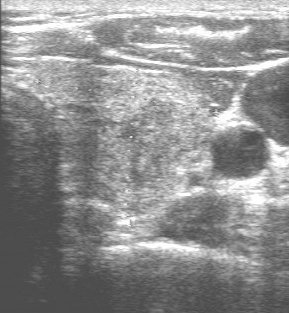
Still image from a thyroid ultrasound examination.
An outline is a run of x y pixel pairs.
A nodule is marked at 155 94 144 102 128 106 121 114 117 127 124 148 128 185 138 193 165 180 170 166 192 153 175 129 176 101 164 100. Cytology from needle biopsy was malignant.